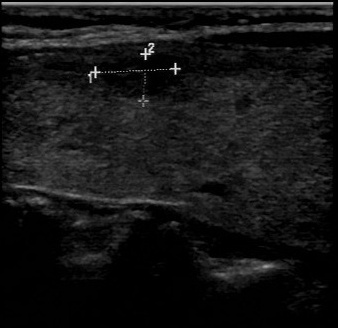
Grey-scale thyroid ultrasound image.
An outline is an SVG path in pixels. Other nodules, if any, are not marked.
Ultrasound: A nodule is marked at M90 58V73L102 89L118 99L134 103H164L187 88L195 73L192 53L182 42L171 40L124 41L105 46Z.
Biopsy: benign.